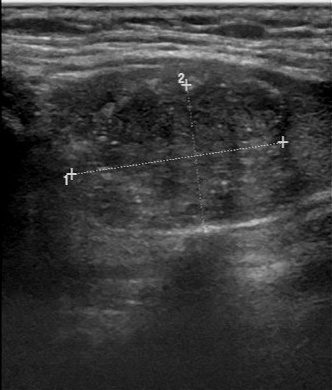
B-mode thyroid ultrasound.
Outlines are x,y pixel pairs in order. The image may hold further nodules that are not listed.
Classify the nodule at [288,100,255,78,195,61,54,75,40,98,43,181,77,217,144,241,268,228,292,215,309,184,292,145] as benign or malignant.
Cytology from needle biopsy was malignant.